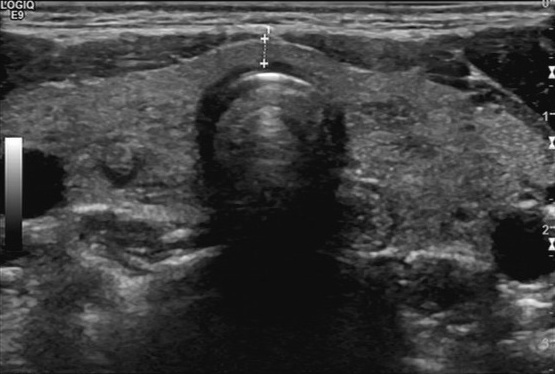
Still image from a thyroid ultrasound examination.
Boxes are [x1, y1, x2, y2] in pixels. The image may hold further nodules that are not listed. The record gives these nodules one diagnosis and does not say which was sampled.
{"nodules": [{"box": [96, 134, 141, 187]}, {"box": [364, 96, 415, 127]}], "recorded_diagnosis": "benign"}